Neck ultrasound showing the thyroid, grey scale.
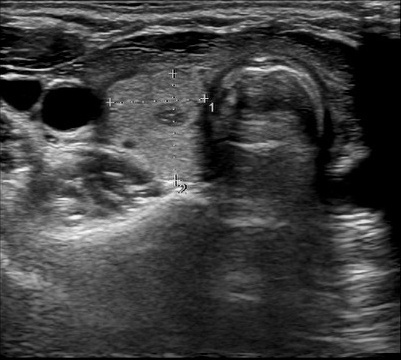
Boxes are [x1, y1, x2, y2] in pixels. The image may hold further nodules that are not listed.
Finding: A nodule is marked at [155, 103, 188, 127].
Diagnosis on record: benign.